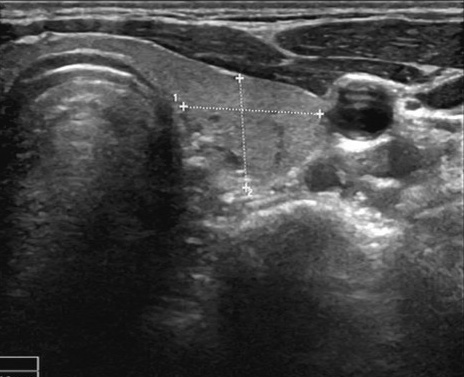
B-mode ultrasound of the thyroid.
Calipers are visible.
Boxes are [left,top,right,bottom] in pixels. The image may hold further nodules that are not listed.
Malignant nodule (needle biopsy): [179,101,287,174].